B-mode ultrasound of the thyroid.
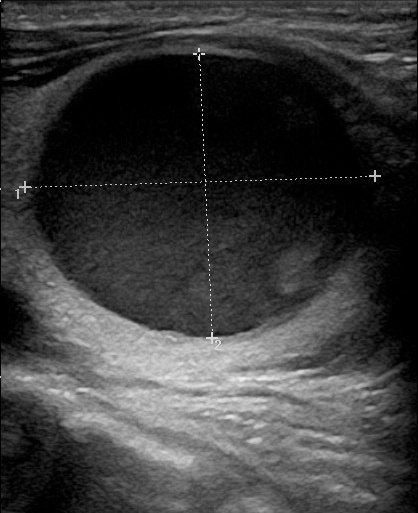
Calipers are visible.
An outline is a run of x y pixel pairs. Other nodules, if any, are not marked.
Findings: A focal thyroid nodule is seen at 101 64 51 111 34 149 29 207 50 264 78 293 167 343 250 340 291 321 322 293 377 212 370 152 325 80 226 55 138 54.
Cytology: benign.